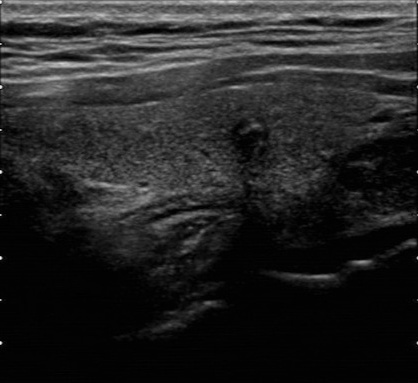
B-mode ultrasound of the thyroid.
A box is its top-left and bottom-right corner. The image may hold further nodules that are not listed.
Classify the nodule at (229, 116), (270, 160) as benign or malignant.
It is recorded as malignant.